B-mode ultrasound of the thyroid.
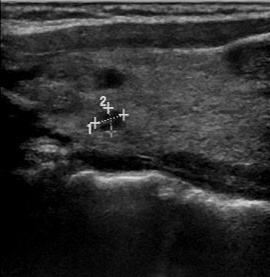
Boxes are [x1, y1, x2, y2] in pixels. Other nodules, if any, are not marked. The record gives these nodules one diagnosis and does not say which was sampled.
{"nodules": [{"box": [91, 63, 125, 89]}, {"box": [93, 103, 126, 134]}], "recorded_diagnosis": "benign"}